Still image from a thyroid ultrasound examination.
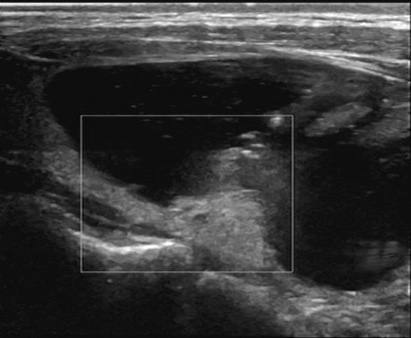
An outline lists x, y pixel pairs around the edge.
Ultrasound: A nodule is marked at [397, 273, 405, 250, 399, 98, 382, 78, 289, 57, 69, 64, 37, 81, 48, 114, 79, 155, 152, 207, 315, 285, 363, 292].
Biopsy: benign.